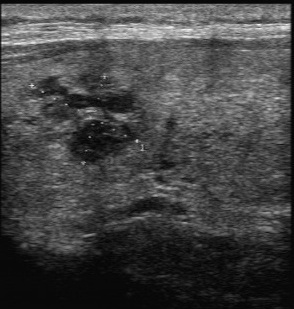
Still image from a thyroid ultrasound examination.
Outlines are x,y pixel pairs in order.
A thyroid nodule, benign on biopsy, at [30,88,26,106,27,124,45,144,66,159,112,158,130,151,139,139,141,111,134,97,101,75,74,74,39,79]. Its width is about two fifths of the image's.